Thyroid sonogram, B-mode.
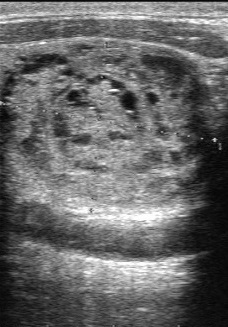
The image carries calipers.
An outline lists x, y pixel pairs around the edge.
Findings: A focal thyroid nodule is seen at [0, 79, 0, 135, 14, 168, 38, 182, 122, 213, 189, 203, 205, 194, 216, 153, 208, 90, 198, 68, 181, 57, 68, 41, 22, 56].
Cytology: benign.